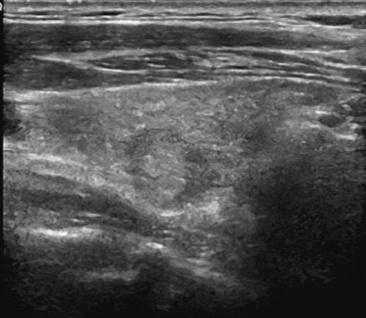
Grey-scale thyroid ultrasound image.
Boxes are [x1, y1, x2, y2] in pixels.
Ultrasound: A nodule is marked at [131, 131, 212, 213].
Biopsy: benign.